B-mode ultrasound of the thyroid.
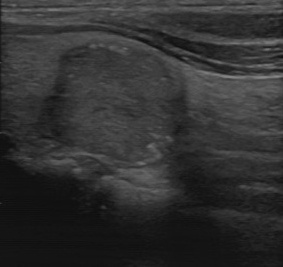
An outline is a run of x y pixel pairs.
A nodule is marked at 56 53 53 78 41 94 35 113 35 133 44 142 136 170 150 169 184 152 191 134 192 115 183 63 93 34 78 38. Malignant on needle biopsy.